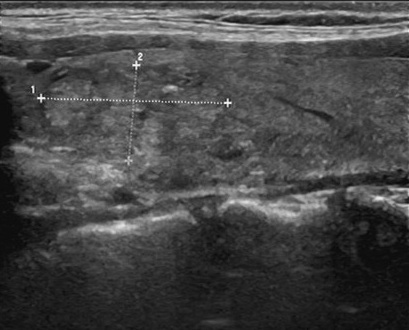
B-mode thyroid ultrasound.
The image carries calipers.
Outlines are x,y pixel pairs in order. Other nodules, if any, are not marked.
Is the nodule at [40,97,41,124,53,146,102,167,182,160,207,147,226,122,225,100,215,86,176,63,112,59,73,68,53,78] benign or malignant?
Cytology from needle biopsy was benign.